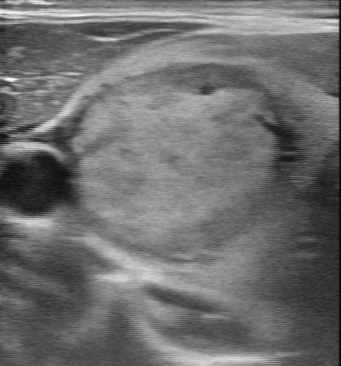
Neck ultrasound showing the thyroid, grey scale.
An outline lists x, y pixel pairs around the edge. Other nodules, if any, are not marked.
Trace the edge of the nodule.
[98, 87, 71, 128, 66, 187, 72, 209, 106, 234, 150, 252, 203, 252, 242, 233, 274, 194, 286, 160, 289, 114, 269, 86, 222, 66, 159, 66]
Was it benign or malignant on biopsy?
Benign.